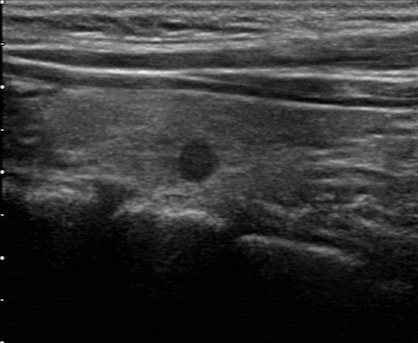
Neck ultrasound showing the thyroid, grey scale.
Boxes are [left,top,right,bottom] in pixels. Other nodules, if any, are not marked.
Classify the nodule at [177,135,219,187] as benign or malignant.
Biopsy result: malignant.